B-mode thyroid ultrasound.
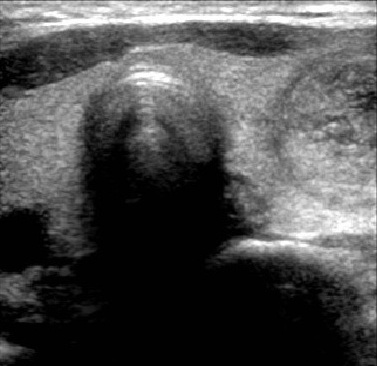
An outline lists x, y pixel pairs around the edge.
Biopsy-proven malignant nodule at [340, 46, 315, 52, 296, 62, 280, 77, 254, 119, 254, 138, 273, 179, 295, 195, 340, 214, 377, 209, 377, 48].